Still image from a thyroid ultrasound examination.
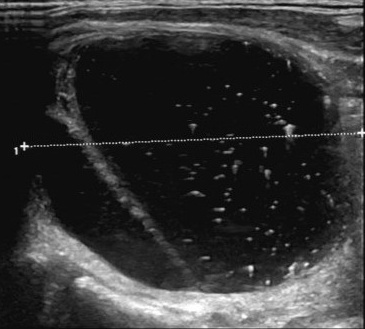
Calipers are visible.
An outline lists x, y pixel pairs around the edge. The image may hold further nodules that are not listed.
Ultrasound: The nodule is at [41, 38, 27, 202, 116, 271, 169, 293, 241, 296, 312, 280, 364, 232, 365, 56, 211, 22, 71, 22].
Biopsy: benign.